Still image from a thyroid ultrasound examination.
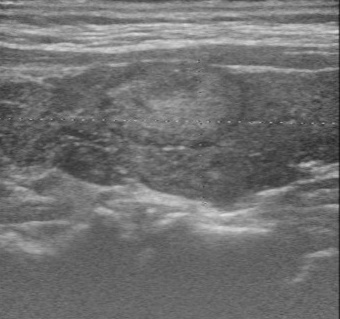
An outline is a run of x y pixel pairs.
Nodule: 102 94 101 119 108 130 118 135 155 142 206 143 214 140 238 122 245 101 243 80 238 73 165 62 122 71 109 82
Biopsy result: benign